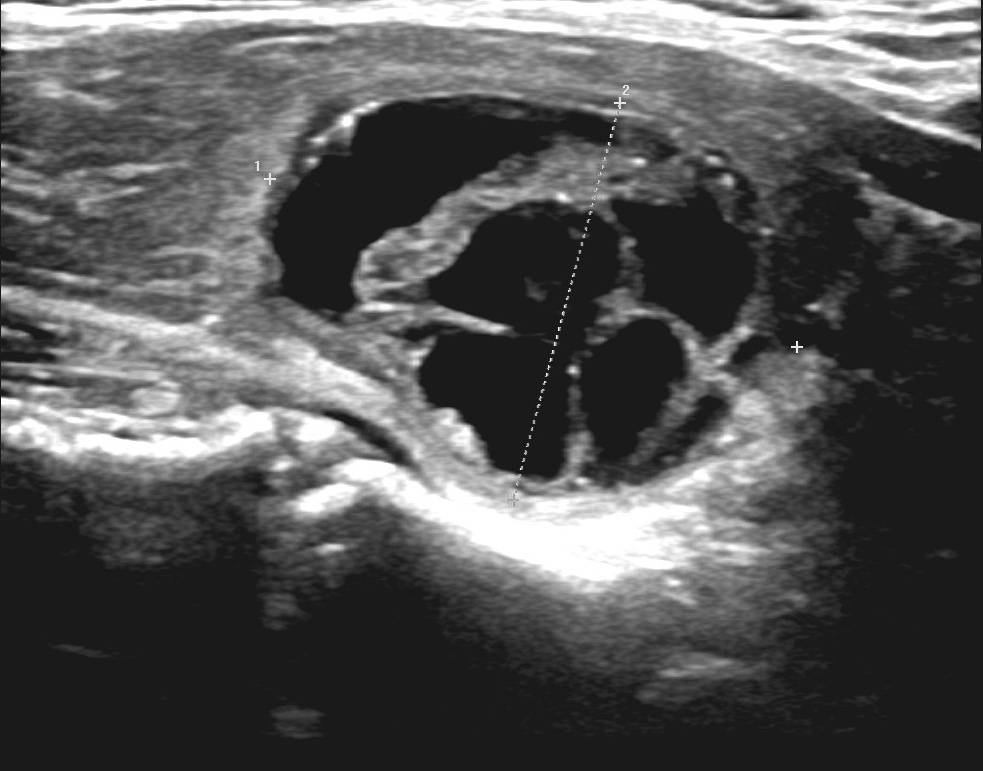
Still image from a thyroid ultrasound examination.
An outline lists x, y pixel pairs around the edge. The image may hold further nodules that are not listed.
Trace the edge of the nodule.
[254, 251, 265, 298, 434, 452, 549, 497, 653, 479, 687, 459, 787, 347, 795, 318, 784, 230, 741, 168, 671, 118, 601, 97, 367, 95, 320, 111, 277, 179]
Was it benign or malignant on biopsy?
Needle biopsy: benign.